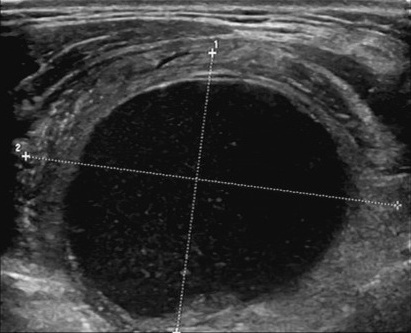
Grey-scale thyroid ultrasound image.
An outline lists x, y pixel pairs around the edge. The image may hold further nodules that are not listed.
Benign nodule (needle biopsy): [321, 112, 268, 84, 210, 74, 153, 82, 103, 108, 76, 141, 54, 190, 53, 230, 74, 279, 114, 318, 161, 332, 206, 331, 325, 281, 362, 225, 368, 183, 352, 143]. It spans about three quarters of the image width.